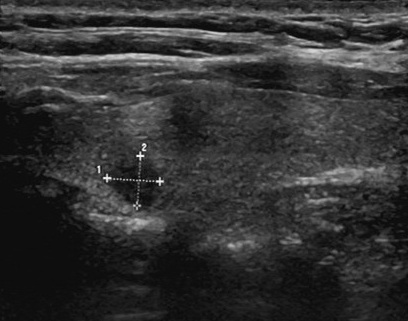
Thyroid sonogram, B-mode.
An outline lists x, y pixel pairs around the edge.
Biopsy-proven benign nodule at [111, 156, 105, 165, 104, 182, 108, 190, 125, 205, 140, 210, 151, 208, 159, 194, 162, 185, 162, 173, 160, 165, 155, 156, 145, 151, 127, 150].